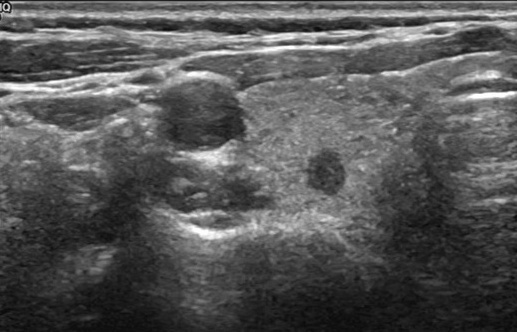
Thyroid sonogram, B-mode.
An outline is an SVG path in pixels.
A nodule is marked at M335 146L323 148L308 155L307 165L306 166L302 164L299 169L305 177V186L315 193L327 198L334 197L340 193L348 180V172L342 161L341 151L339 147Z. Needle biopsy: malignant.